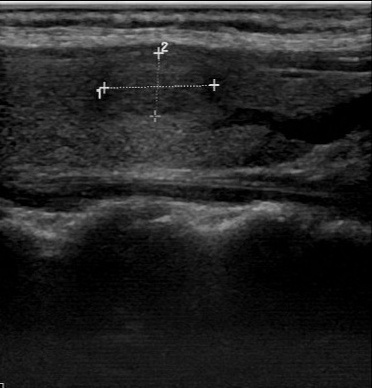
Thyroid sonogram, B-mode.
Calipers are visible.
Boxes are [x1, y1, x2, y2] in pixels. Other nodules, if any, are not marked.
Thyroid nodule: [82, 47, 227, 123]. Cytology from needle biopsy was malignant.